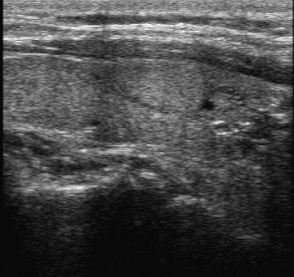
Still image from a thyroid ultrasound examination.
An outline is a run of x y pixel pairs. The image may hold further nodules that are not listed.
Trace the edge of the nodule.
204 81 199 69 185 63 144 65 116 70 117 99 139 109 154 113 192 115 198 112 203 103
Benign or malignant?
Cytology from needle biopsy was benign.